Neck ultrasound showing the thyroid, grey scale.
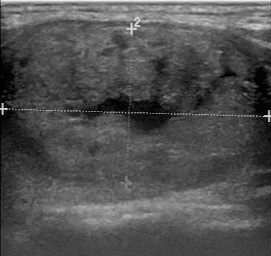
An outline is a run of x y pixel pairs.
There is a thyroid nodule at 3 47 0 102 9 153 31 175 80 200 114 206 213 191 271 166 270 47 182 23 51 18 30 22. It was benign on biopsy.